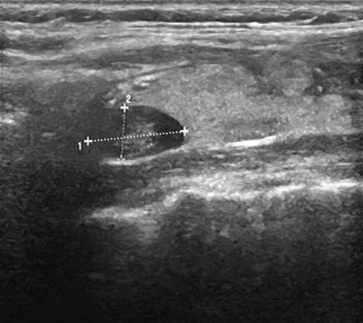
B-mode ultrasound of the thyroid.
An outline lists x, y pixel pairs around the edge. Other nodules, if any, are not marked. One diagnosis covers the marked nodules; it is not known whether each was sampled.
{"nodules": [{"outline": [86, 115, 84, 140, 90, 152, 107, 158, 143, 161, 183, 144, 185, 131, 182, 123, 164, 109, 144, 102, 121, 102, 95, 106]}, {"outline": [255, 62, 254, 79, 270, 94, 293, 94, 316, 89, 318, 77, 308, 61, 303, 58, 289, 54, 266, 54]}], "recorded_diagnosis": "benign"}